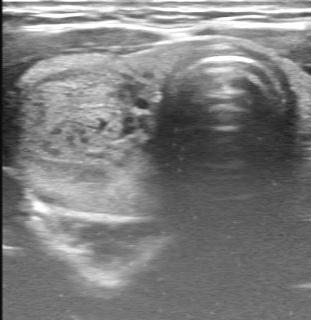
Still image from a thyroid ultrasound examination.
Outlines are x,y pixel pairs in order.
Ultrasound: A nodule is marked at [26,89,13,116,17,146,26,161,49,174,101,181,134,171,152,140,163,97,159,90,133,78,94,71,51,74].
Biopsy: benign.